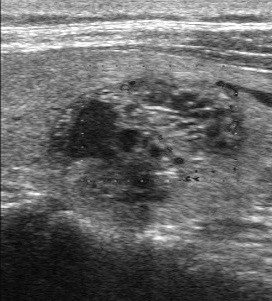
Thyroid sonogram, B-mode.
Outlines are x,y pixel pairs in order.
There is a thyroid nodule at [222,87,182,76,131,75,79,88,59,107,49,127,41,172,44,199,79,222,131,233,161,229,222,174,249,141,248,117]. It was benign on biopsy.